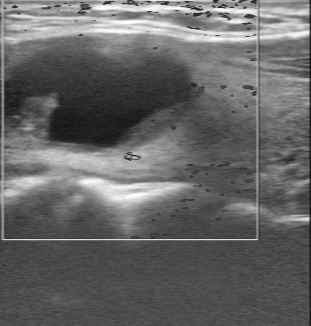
Thyroid ultrasound.
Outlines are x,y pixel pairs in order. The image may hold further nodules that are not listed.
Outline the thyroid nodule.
[2,93,4,116,17,130,47,145,81,153,138,147,160,138,191,99,192,70,178,52,146,39,65,35,20,52,6,72]
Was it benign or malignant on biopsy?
Benign.